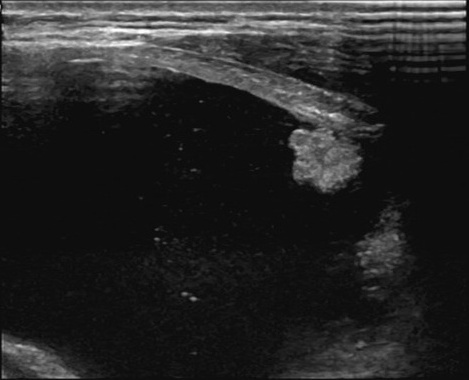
Grey-scale thyroid ultrasound image.
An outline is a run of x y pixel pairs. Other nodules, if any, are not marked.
Nodule: 3 66 3 343 78 380 276 379 345 338 362 310 374 207 367 150 344 127 168 65
Biopsy result: benign